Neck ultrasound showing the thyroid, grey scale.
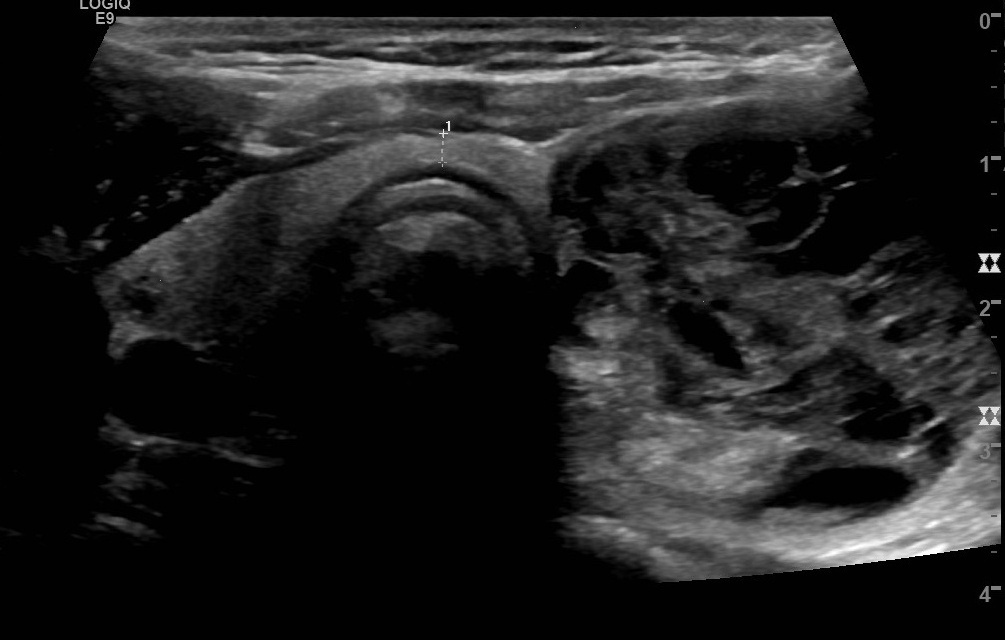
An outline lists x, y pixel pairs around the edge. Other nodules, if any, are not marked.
{"nodules": [{"outline": [580, 139, 553, 179, 562, 298, 617, 396, 624, 468, 683, 506, 761, 526, 839, 526, 957, 469, 987, 370, 971, 318, 830, 113, 696, 113]}], "biopsy": "benign"}